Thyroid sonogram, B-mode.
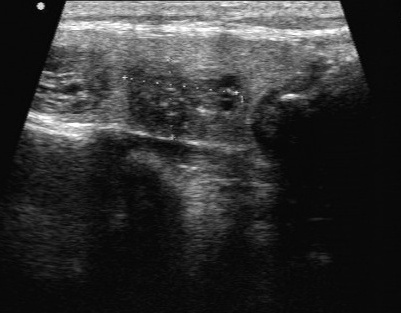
Calipers have been placed.
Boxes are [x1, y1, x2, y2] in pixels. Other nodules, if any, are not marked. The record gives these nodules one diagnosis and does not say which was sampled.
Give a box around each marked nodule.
Two nodules are marked, from left to right: [29, 45, 113, 114]; [121, 56, 252, 145].
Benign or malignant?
One diagnosis is recorded for this image: malignant.